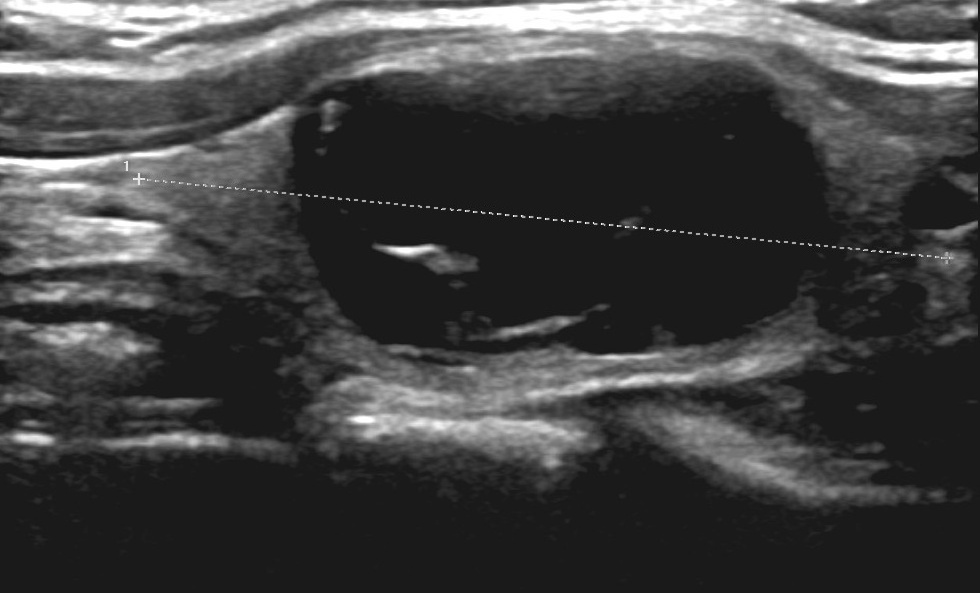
Still image from a thyroid ultrasound examination.
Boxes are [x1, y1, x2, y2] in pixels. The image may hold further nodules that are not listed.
{"nodules": [{"box": [290, 48, 842, 366]}], "biopsy": "benign"}